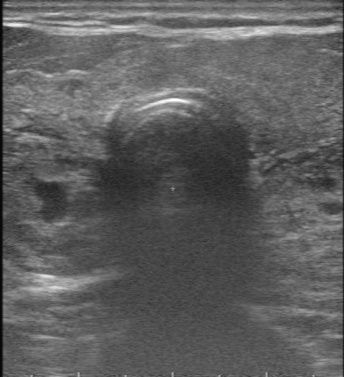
Still image from a thyroid ultrasound examination.
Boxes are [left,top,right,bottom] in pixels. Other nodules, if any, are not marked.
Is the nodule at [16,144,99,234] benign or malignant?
Benign.